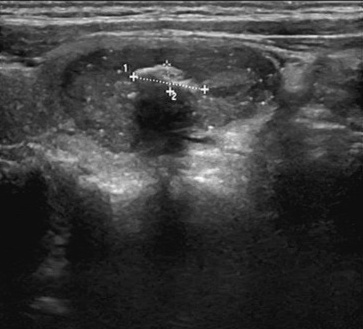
Neck ultrasound showing the thyroid, grey scale.
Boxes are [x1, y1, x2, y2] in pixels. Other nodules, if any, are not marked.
{"nodules": [{"box": [60, 43, 279, 152]}], "biopsy": "benign"}